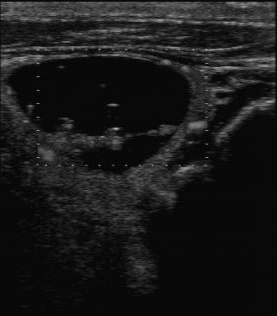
Thyroid sonogram, B-mode.
The image carries calipers.
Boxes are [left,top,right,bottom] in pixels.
Findings: A focal thyroid nodule is seen at [0,53,191,178].
Cytology: malignant.